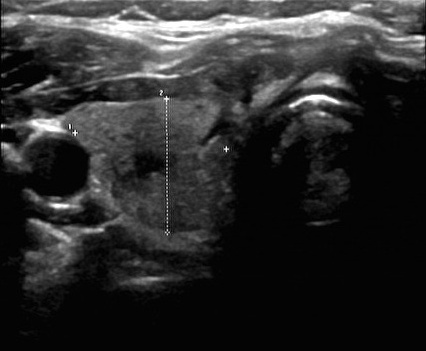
Thyroid sonogram, B-mode.
The image carries calipers.
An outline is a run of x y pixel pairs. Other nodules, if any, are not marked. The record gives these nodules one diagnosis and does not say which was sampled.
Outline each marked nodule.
There are two marked nodules (left to right): 147 98 132 104 121 114 105 151 103 186 116 211 129 220 156 231 191 231 209 217 221 191 226 156 224 138 216 123 190 99 181 96; 297 52 280 48 268 48 244 56 218 70 212 81 213 88 221 96 234 98 243 96 265 84 281 82 287 79 295 69.
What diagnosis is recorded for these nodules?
The diagnosis recorded for this image is benign.